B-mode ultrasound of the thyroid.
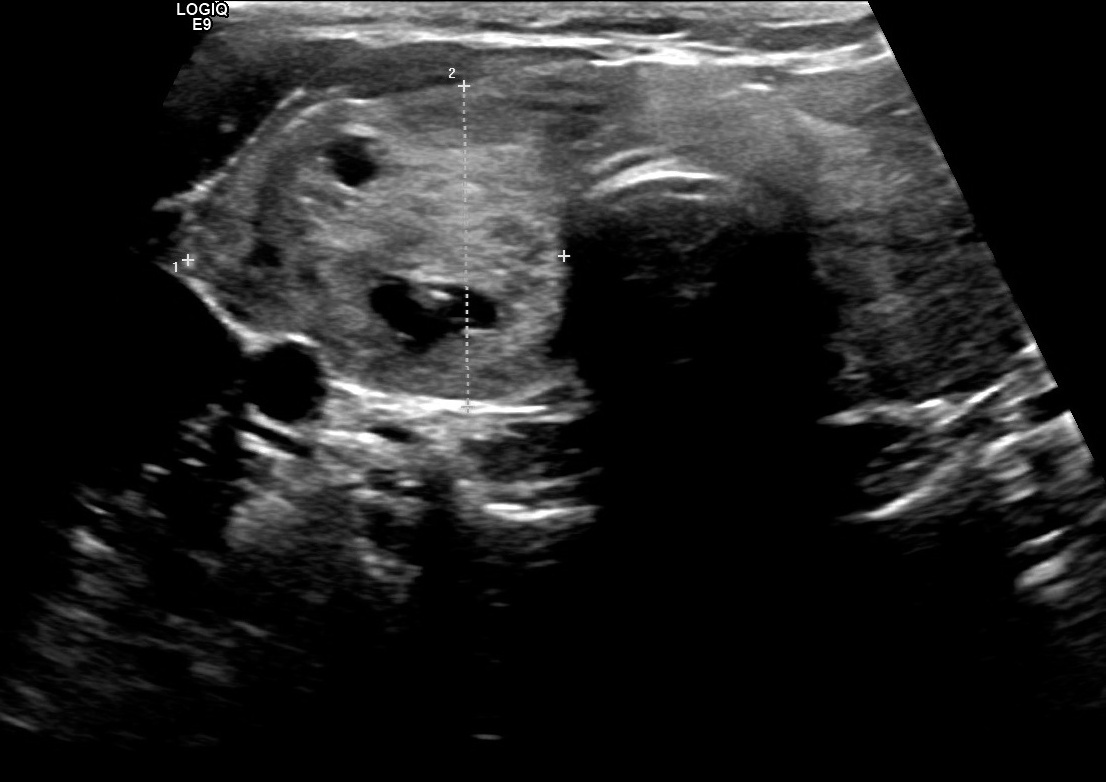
Calipers are visible.
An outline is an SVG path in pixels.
A nodule is marked at M640 64L555 55L369 92L320 81L287 90L192 191L175 237L184 266L229 321L320 345L331 380L521 411L584 409L564 339L559 237L595 164L657 137Z. Its width is about two fifths of the image's. Cytology from needle biopsy was benign.